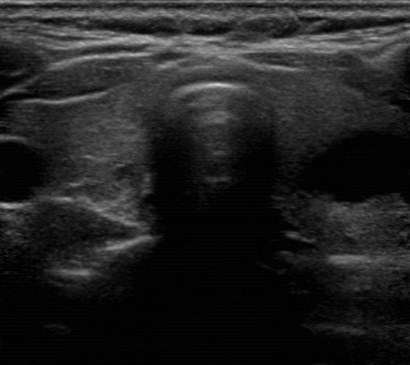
B-mode ultrasound of the thyroid.
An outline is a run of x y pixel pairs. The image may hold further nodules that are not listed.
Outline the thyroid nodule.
409 138 369 125 347 128 322 136 307 145 299 159 289 191 304 189 319 197 352 206 401 192 410 179
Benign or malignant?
Benign.